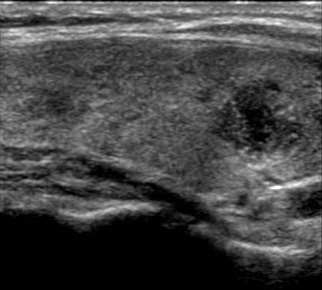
Grey-scale thyroid ultrasound image.
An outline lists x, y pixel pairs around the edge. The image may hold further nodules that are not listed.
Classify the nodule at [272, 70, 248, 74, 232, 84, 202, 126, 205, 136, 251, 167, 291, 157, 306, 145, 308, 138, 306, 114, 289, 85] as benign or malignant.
Malignant on needle biopsy.